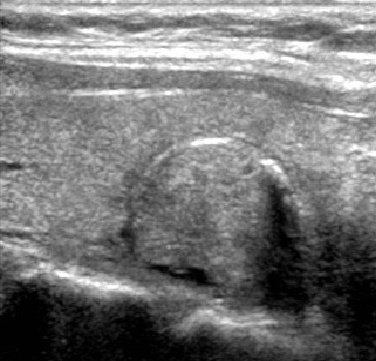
B-mode thyroid ultrasound.
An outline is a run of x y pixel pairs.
Benign nodule (needle biopsy): 154 144 118 188 113 224 126 279 255 315 282 313 296 301 308 280 314 233 293 172 257 140 239 134 201 132.